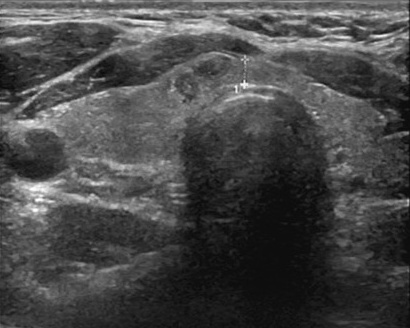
Grey-scale thyroid ultrasound image.
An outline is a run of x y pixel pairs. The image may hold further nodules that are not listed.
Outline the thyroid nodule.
241 63 224 54 200 58 176 66 169 75 164 87 184 105 196 103 218 90 232 86 241 74
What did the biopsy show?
Malignant.